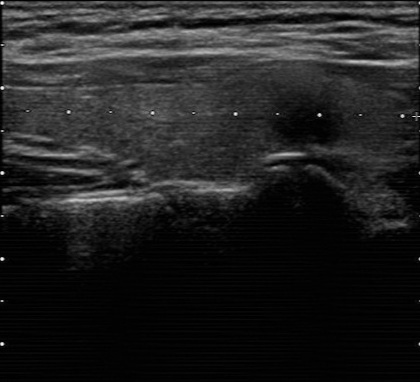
Neck ultrasound showing the thyroid, grey scale.
Calipers have been placed.
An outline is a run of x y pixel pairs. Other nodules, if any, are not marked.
A nodule is marked at 265 105 264 124 270 136 285 146 294 149 322 149 334 144 339 134 341 119 335 107 322 93 301 89 285 91 272 96. Its width is about a sixth of the image's. Needle biopsy: benign.